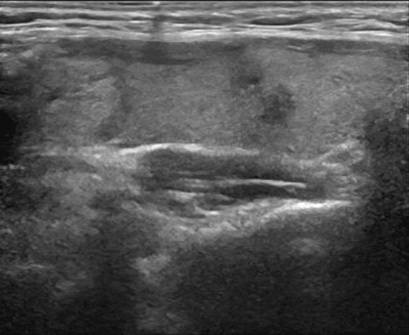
B-mode ultrasound of the thyroid.
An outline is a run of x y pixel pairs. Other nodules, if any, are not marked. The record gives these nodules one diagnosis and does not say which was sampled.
Nodule: 229 76 232 92 253 95 258 102 257 118 259 126 280 125 293 121 299 109 295 98 283 87 263 88 261 65 248 59 (lobed; may hold touching nodules)
Recorded diagnosis: malignant (for the image as a whole)